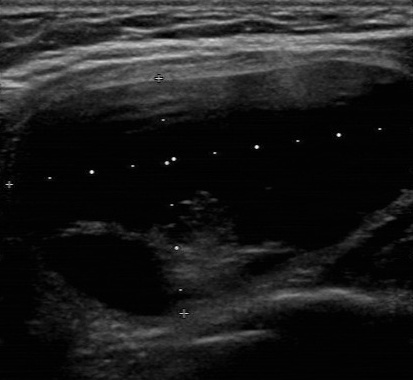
B-mode thyroid ultrasound.
The image carries calipers.
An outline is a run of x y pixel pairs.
Biopsy-proven benign nodule at 413 78 332 56 85 87 0 115 0 211 66 281 127 318 315 288 413 240.